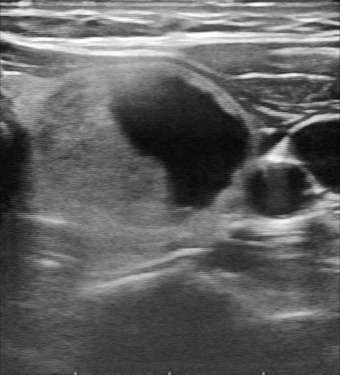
Neck ultrasound showing the thyroid, grey scale.
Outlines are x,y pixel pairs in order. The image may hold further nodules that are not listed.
nodule: [65,72,38,106,29,144,53,191,87,214,140,232,167,230,213,209,255,156,245,116,229,109,219,93,192,73,155,63]
biopsy: malignant